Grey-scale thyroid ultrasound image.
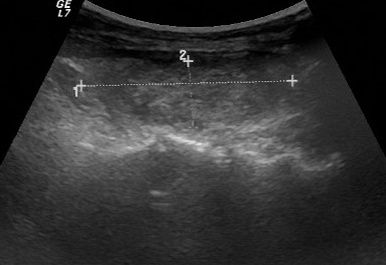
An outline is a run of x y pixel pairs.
Biopsy-proven benign nodule at 276 84 259 73 210 62 176 67 137 64 119 83 122 101 132 111 160 124 193 134 215 131 235 121 268 112 276 98.